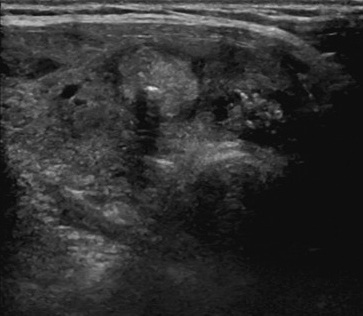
Thyroid sonogram, B-mode.
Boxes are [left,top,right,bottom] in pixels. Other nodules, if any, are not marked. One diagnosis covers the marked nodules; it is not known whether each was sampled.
There are two marked nodules (left to right): [109,43,198,121]; [211,84,286,143]. The diagnosis recorded for this image is malignant.